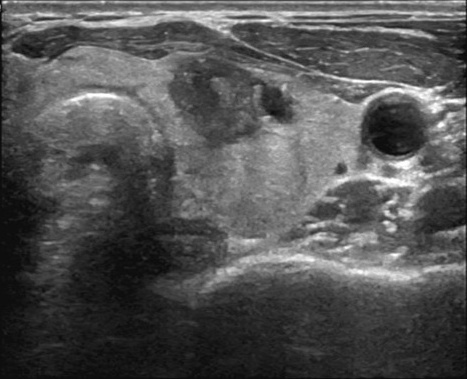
B-mode ultrasound of the thyroid.
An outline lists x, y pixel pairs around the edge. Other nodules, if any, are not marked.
{"nodules": [{"outline": [168, 85, 174, 110, 210, 148, 231, 149, 242, 140, 291, 128, 290, 107, 282, 92, 265, 78, 222, 60, 192, 57, 180, 64]}], "biopsy": "malignant"}